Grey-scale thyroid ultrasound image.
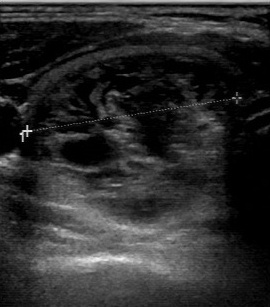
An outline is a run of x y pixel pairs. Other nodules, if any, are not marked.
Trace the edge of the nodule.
60 70 34 90 16 118 19 158 77 206 132 230 170 228 201 205 226 164 241 119 241 95 222 62 207 52 102 55
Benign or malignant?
Benign.